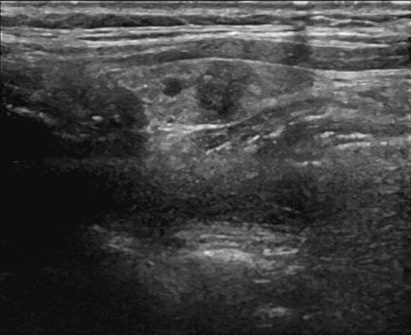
B-mode ultrasound of the thyroid.
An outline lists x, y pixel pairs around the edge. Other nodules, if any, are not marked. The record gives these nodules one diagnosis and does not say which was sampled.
Findings: A lobed area that may be several touching nodules is marked at [268, 89, 251, 65, 231, 58, 211, 59, 194, 73, 158, 78, 158, 92, 169, 99, 185, 89, 193, 89, 191, 92, 197, 105, 196, 111, 183, 124, 223, 127, 249, 117, 248, 108, 242, 102, 246, 96, 265, 99].
Recorded diagnosis: malignant, recorded for the image as a whole.